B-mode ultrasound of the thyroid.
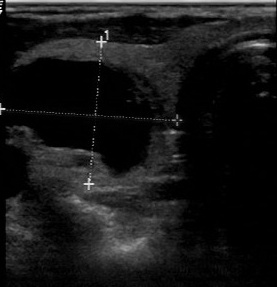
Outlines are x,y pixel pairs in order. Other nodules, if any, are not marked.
Nodule: [7,71,6,140,34,148,95,155,103,161,105,175,122,179,140,169,149,144,171,119,153,82,128,65,76,55,41,55,23,60]
Biopsy result: benign